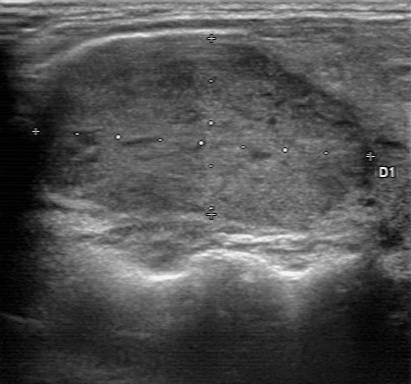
B-mode ultrasound of the thyroid.
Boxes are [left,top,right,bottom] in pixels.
Biopsy-proven benign nodule at [32,34,364,230].